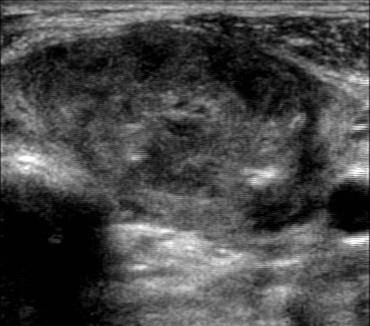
B-mode ultrasound of the thyroid.
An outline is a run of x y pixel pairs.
Malignant nodule (needle biopsy): 0 67 0 134 78 168 107 223 169 230 244 258 293 260 315 248 340 182 369 146 370 106 272 44 232 32 145 21 53 34.